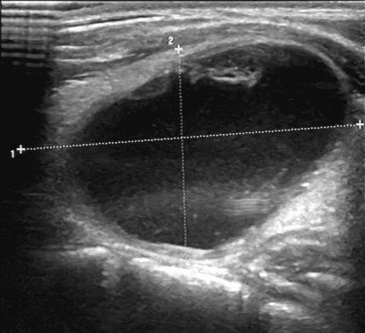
B-mode ultrasound of the thyroid.
Calipers are visible.
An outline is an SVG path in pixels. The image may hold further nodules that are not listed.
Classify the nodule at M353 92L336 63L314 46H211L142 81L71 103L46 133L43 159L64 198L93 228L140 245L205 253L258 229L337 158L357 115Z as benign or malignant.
Cytology from needle biopsy was benign.